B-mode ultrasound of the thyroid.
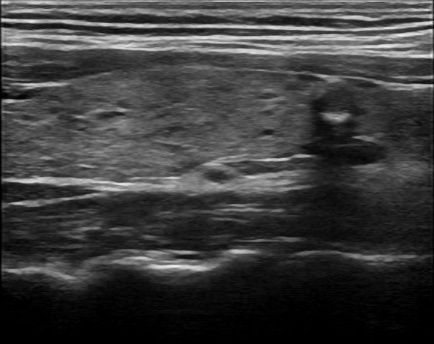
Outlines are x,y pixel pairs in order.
The nodule is at [316,91,312,105,313,120,325,126,344,126,355,107,352,91,343,86,327,86]. Recorded diagnosis: benign.